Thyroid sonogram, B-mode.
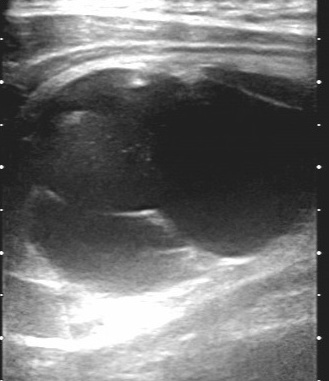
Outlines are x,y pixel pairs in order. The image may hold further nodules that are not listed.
Nodule: [299,66,253,52,126,48,82,57,39,80,11,130,12,251,24,287,60,299,118,302,219,284,269,262,298,231,312,198,311,104]
Biopsy result: benign